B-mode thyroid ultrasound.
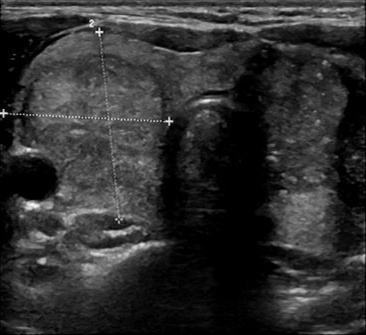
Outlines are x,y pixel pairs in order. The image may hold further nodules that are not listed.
Findings: There is a thyroid nodule at [36,59,11,119,19,122,20,144,48,155,57,172,53,205,46,212,65,217,105,210,109,218,161,212,165,136,174,112,174,93,165,75,147,60,118,53,48,53].
Cytology: malignant.